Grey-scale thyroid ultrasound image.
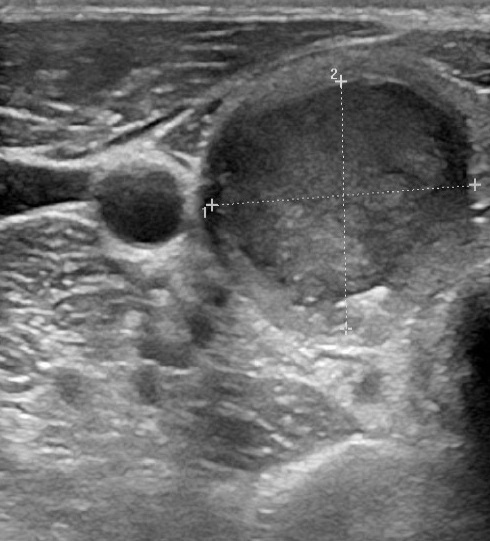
Calipers have been placed.
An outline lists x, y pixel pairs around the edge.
Finding: Thyroid nodule: [304, 50, 256, 71, 216, 106, 188, 171, 190, 223, 207, 268, 257, 321, 307, 350, 374, 350, 432, 313, 490, 261, 490, 101, 424, 60]. It spans about three fifths of the image width.
Biopsy outcome: benign.